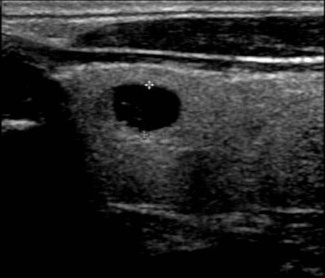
Grey-scale thyroid ultrasound image.
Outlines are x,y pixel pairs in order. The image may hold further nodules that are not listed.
There is a thyroid nodule at [95,101,93,115,97,123,101,127,124,137,150,137,164,133,175,125,180,111,180,97,178,93,150,79,125,80,104,87]. Needle biopsy: benign.